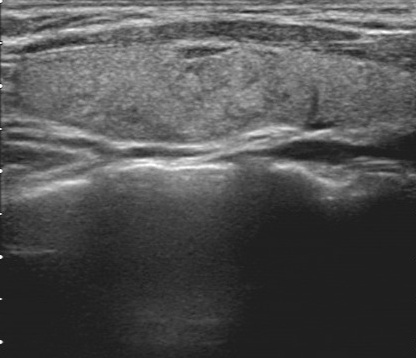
Grey-scale thyroid ultrasound image.
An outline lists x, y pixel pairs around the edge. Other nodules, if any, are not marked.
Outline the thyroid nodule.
[124, 67, 149, 117, 174, 132, 197, 132, 254, 119, 274, 109, 281, 85, 271, 57, 243, 43, 181, 40, 147, 44]
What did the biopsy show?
Benign.